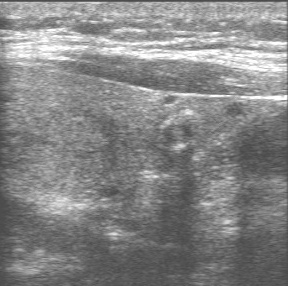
Thyroid sonogram, B-mode.
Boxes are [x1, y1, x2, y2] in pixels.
Thyroid nodule: [155, 118, 200, 154]. Needle biopsy: benign.